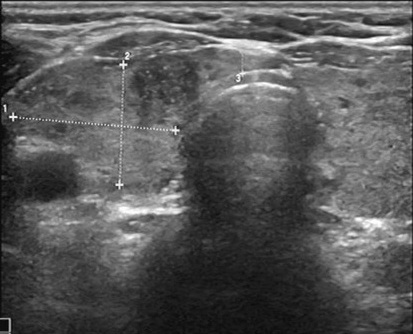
B-mode ultrasound of the thyroid.
Calipers have been placed.
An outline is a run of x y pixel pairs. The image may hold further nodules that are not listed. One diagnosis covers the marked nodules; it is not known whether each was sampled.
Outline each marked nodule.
There are two marked nodules (left to right): 17 92 12 108 13 124 19 131 30 137 57 145 73 144 80 141 102 109 104 103 101 98 89 90 55 80 32 82; 194 54 183 50 154 51 139 56 130 64 126 74 126 87 129 108 137 126 151 132 172 132 184 127 194 119 199 108 203 86 201 70.
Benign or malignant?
One diagnosis is recorded for this image: malignant.